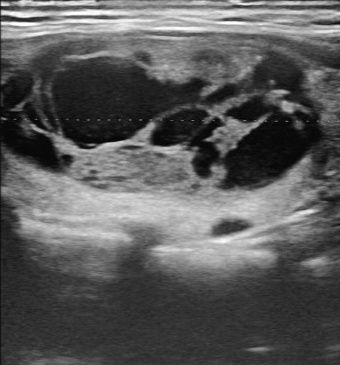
B-mode ultrasound of the thyroid.
Calipers have been placed.
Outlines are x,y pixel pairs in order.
Ultrasound: Thyroid nodule: [326,111,310,70,292,52,232,38,159,51,62,40,0,84,0,143,47,173,120,196,214,197,279,184,324,138].
Biopsy: benign.